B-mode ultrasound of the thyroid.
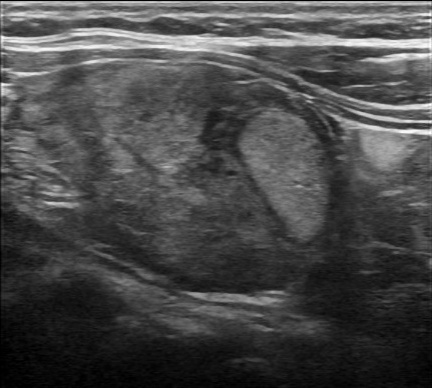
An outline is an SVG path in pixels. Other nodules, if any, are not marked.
nodule: M1 72L0 206L183 294L299 295L335 269L347 157L341 128L311 99L251 72L107 58Z
biopsy: benign